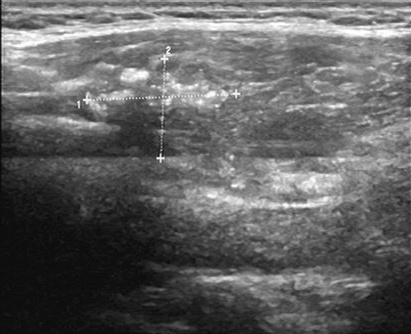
Grey-scale thyroid ultrasound image.
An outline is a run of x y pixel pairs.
Malignant nodule (needle biopsy): 265 77 214 58 213 47 203 45 149 56 144 63 120 70 107 83 88 85 74 111 88 121 105 123 111 128 112 144 135 155 223 157 239 124 244 104 242 84.